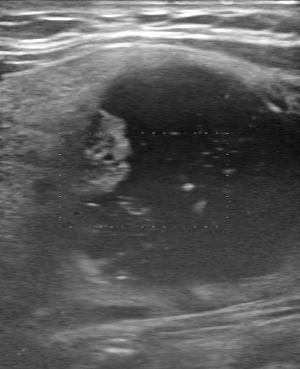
Neck ultrasound showing the thyroid, grey scale.
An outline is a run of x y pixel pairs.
A nodule is marked at 79 84 33 186 59 283 82 291 219 293 276 280 300 254 299 82 188 47 136 44. Biopsy result: benign.